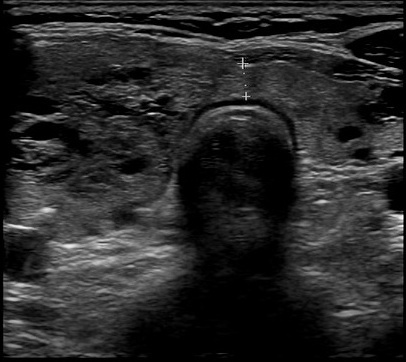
B-mode ultrasound of the thyroid.
The image carries calipers.
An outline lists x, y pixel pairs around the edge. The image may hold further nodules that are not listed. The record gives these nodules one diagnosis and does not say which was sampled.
Ultrasound: Two nodules are marked, from left to right: [212, 68, 197, 55, 100, 62, 47, 77, 28, 92, 6, 125, 5, 159, 16, 188, 39, 206, 79, 214, 147, 204, 165, 186, 188, 134, 216, 88]; [361, 128, 353, 124, 346, 125, 338, 128, 335, 131, 335, 137, 338, 140, 346, 142, 358, 137].
Diagnosis: benign, recorded for the image as a whole.